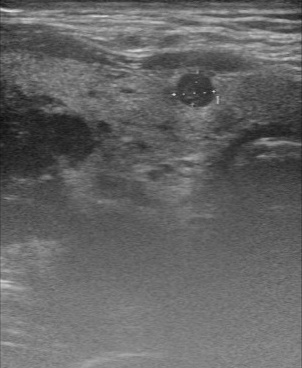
B-mode thyroid ultrasound.
Calipers are visible.
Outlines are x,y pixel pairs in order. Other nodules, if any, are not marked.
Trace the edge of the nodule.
[214,69,207,67,199,71,187,71,179,75,174,82,161,89,159,93,159,102,166,108,199,109,207,106,215,98,213,78,216,73]
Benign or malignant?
Needle biopsy: malignant.